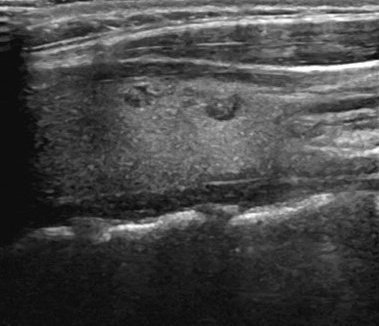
Neck ultrasound showing the thyroid, grey scale.
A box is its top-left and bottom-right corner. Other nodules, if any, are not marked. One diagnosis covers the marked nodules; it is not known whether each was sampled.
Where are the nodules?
There are two marked nodules (left to right): (122, 81), (159, 110); (204, 94), (245, 122).
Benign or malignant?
The diagnosis recorded for this image is benign.